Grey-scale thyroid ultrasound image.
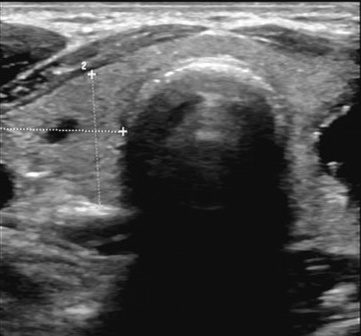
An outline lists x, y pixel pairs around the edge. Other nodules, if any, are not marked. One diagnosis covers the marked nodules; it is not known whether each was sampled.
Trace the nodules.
Two nodules are marked, from left to right: [77, 116, 68, 114, 60, 115, 51, 121, 42, 134, 49, 142, 64, 140, 80, 125]; [349, 100, 331, 110, 315, 127, 315, 144, 321, 157, 342, 185, 351, 186, 352, 180, 350, 142, 353, 112, 349, 105].
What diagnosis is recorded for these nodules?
One diagnosis is recorded for this image: benign.